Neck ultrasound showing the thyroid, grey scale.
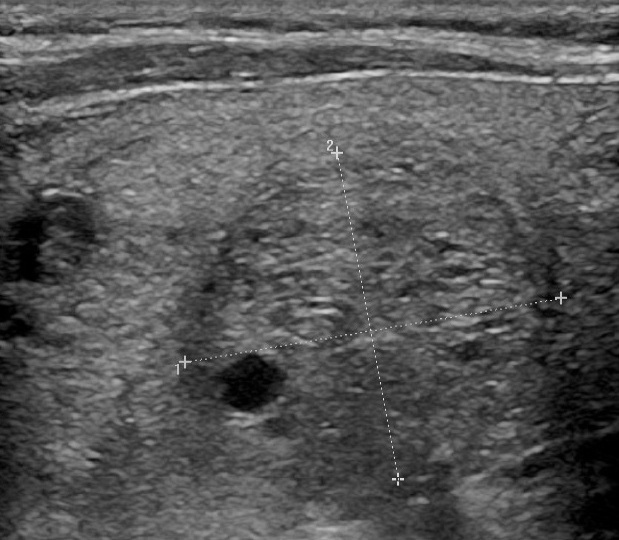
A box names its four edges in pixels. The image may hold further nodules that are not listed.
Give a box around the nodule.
left=179, top=134, right=556, bottom=476
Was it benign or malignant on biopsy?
Benign.